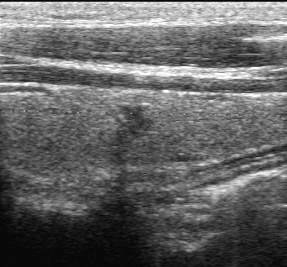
Grey-scale thyroid ultrasound image.
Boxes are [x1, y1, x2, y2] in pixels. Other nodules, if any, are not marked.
A nodule is marked at [98, 102, 156, 147].